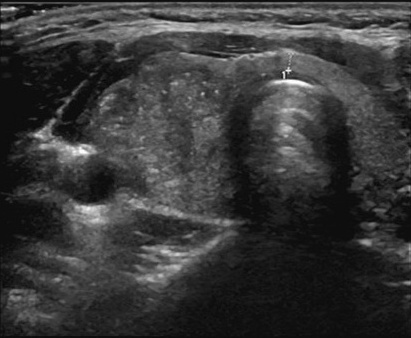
Still image from a thyroid ultrasound examination.
The image carries calipers.
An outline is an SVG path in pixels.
Findings: A nodule is marked at M159 50L141 59L133 72L112 80L80 111L75 145H85L110 162L114 190L127 189L183 214L219 220L234 212L240 190L231 131L241 87L227 73L180 50Z.
Cytology: malignant.